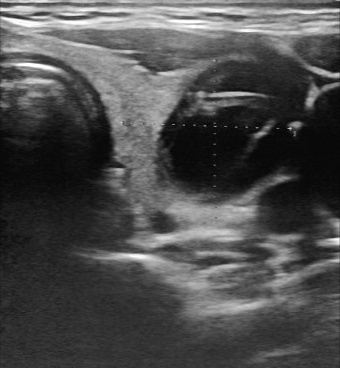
Grey-scale thyroid ultrasound image.
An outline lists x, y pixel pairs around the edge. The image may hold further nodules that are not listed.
{"nodules": [{"outline": [250, 61, 226, 57, 207, 64, 168, 113, 156, 145, 155, 175, 159, 185, 180, 189, 206, 205, 223, 205, 246, 196, 256, 183, 275, 178, 299, 122, 295, 99, 288, 81]}], "biopsy": "benign"}